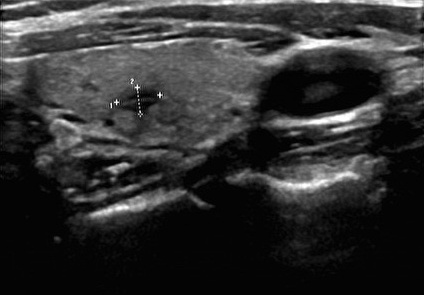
Still image from a thyroid ultrasound examination.
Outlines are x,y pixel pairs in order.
A focal thyroid nodule is seen at [163,97,160,90,154,87,140,85,130,87,120,92,116,96,114,106,123,112,143,115,159,107]. It spans about an eighth of the image width. The diagnosis on record is benign.